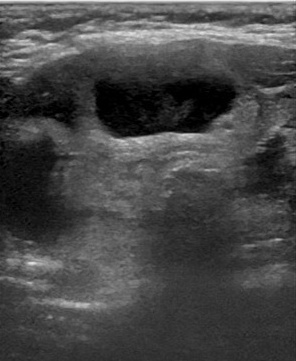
Grey-scale thyroid ultrasound image.
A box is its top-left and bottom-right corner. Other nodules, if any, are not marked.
A nodule is marked at (0, 40), (272, 163). Biopsy result: benign.